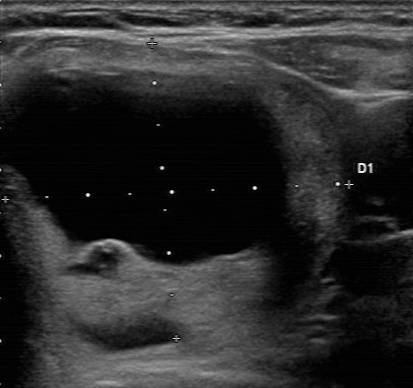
Thyroid sonogram, B-mode.
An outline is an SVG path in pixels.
A thyroid nodule, benign on biopsy, at M4 117L6 156L64 249L113 242L154 262L198 261L263 243L284 215L286 139L271 111L238 86L135 71L60 75L31 85Z.